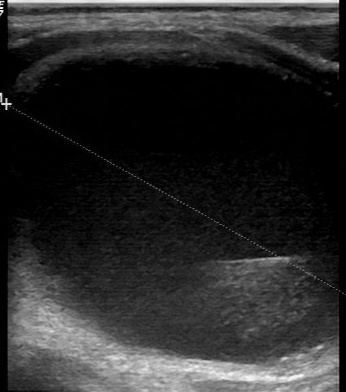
Neck ultrasound showing the thyroid, grey scale.
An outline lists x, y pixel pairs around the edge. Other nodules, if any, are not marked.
{"nodules": [{"outline": [24, 66, 2, 112, 5, 178, 23, 248, 53, 302, 114, 340, 159, 354, 271, 362, 314, 344, 335, 319, 341, 105, 329, 81, 264, 44, 75, 40]}], "biopsy": "benign"}